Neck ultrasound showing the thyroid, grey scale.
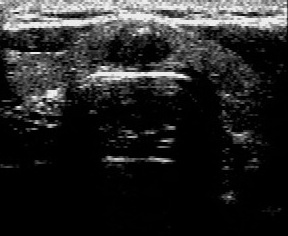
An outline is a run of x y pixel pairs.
Malignant nodule (needle biopsy): 104 48 104 61 117 65 146 67 165 62 171 53 170 43 157 23 131 22 119 25.